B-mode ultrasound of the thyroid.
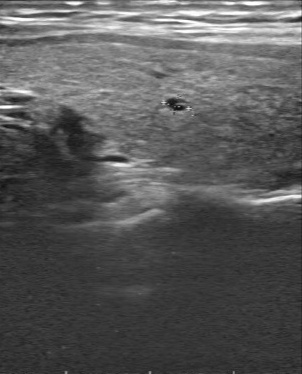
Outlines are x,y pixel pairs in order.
Findings: A nodule is marked at [165,98,165,102,170,111,186,112,190,109,191,104,186,98,180,95,170,95].
Recorded diagnosis: benign.